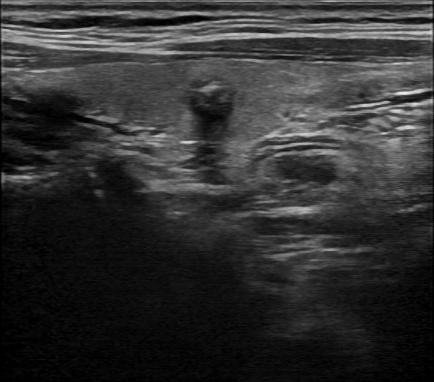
Still image from a thyroid ultrasound examination.
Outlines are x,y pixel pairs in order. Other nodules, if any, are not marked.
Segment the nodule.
[192,82,186,90,185,94,188,105,197,115,219,117,227,113,235,102,237,92,233,84,226,80,206,79]
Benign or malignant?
It is recorded as malignant.